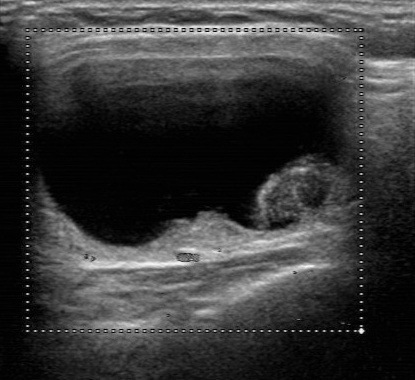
Thyroid ultrasound.
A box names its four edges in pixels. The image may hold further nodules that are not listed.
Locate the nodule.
left=30, top=53, right=351, bottom=271
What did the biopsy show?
Cytology from needle biopsy was benign.